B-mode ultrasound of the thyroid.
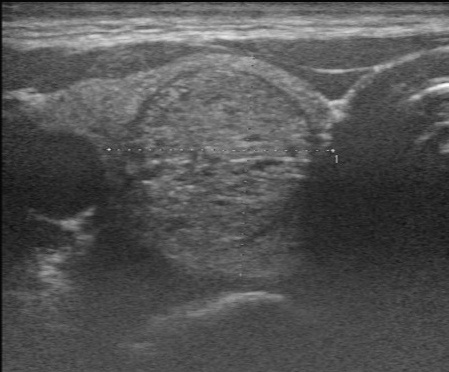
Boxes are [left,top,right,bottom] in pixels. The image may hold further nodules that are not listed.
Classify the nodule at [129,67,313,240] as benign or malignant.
Benign.